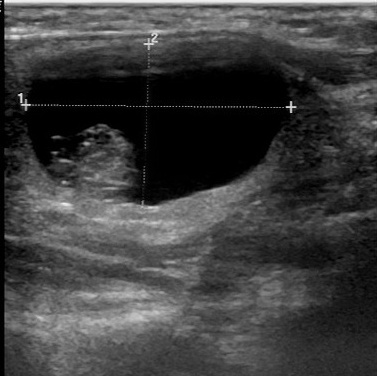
Thyroid sonogram, B-mode.
The image carries calipers.
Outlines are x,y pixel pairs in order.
Finding: A focal thyroid nodule is seen at [21,77,23,122,43,168,82,193,122,202,165,203,246,176,277,149,293,108,282,67,248,42,78,44,38,58].
Biopsy outcome: benign.